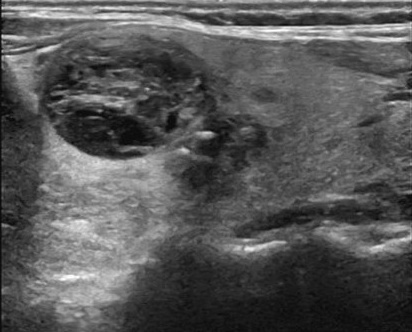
Still image from a thyroid ultrasound examination.
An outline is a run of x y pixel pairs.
The nodule is at 32 56 27 90 37 95 37 113 61 139 102 161 160 156 179 186 200 194 242 177 270 150 265 126 230 82 172 36 160 39 150 30 89 27. Malignant on needle biopsy.